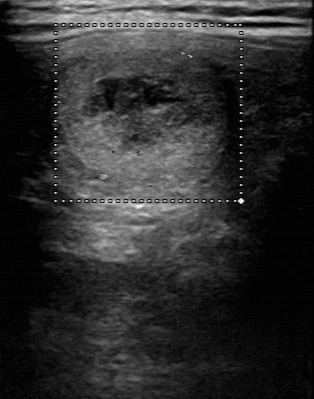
Still image from a thyroid ultrasound examination.
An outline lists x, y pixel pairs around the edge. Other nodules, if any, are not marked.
{"nodules": [{"outline": [37, 86, 34, 129, 41, 157, 75, 195, 87, 200, 151, 208, 220, 190, 249, 165, 249, 94, 237, 70, 215, 57, 173, 48, 83, 49, 55, 62]}], "biopsy": "benign"}